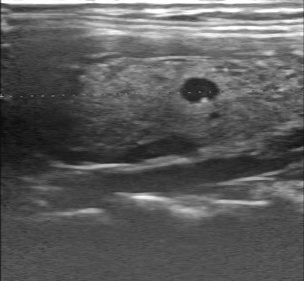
B-mode thyroid ultrasound.
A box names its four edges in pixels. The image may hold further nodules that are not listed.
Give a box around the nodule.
left=178, top=77, right=219, bottom=103
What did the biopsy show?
It was benign on biopsy.